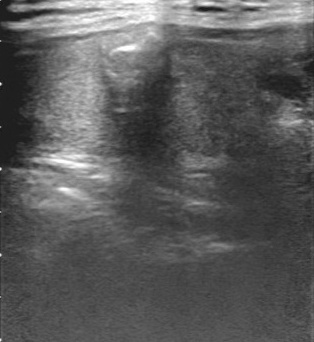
B-mode ultrasound of the thyroid.
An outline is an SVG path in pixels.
Malignant nodule (needle biopsy): M173 59L159 53L153 46L139 42L110 45L100 49L96 57L95 74L106 108L121 115L134 114L171 96L176 83Z.